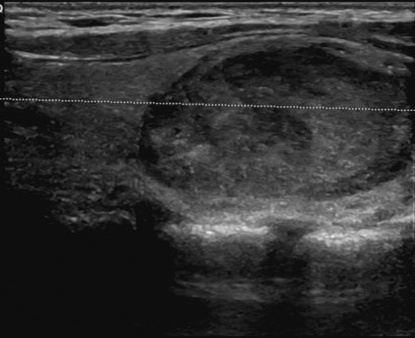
Grey-scale thyroid ultrasound image.
The image carries calipers.
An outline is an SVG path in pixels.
There is a thyroid nodule at M141 115L137 144L146 166L163 183L203 198L247 204H327L375 191L405 157L411 125L406 97L394 76L342 54L287 48L205 60L157 92Z. It spans about two thirds of the image width. It was benign on biopsy.